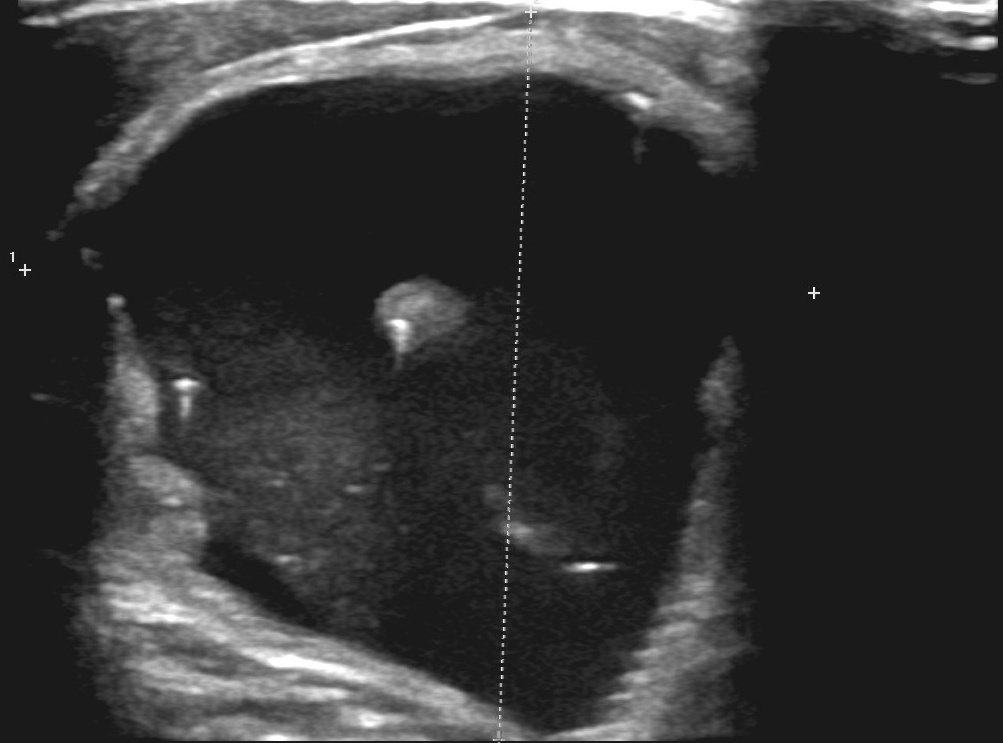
Still image from a thyroid ultrasound examination.
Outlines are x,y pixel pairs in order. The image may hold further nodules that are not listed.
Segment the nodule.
[126,128,57,196,47,292,97,504,194,609,263,648,547,727,647,667,753,564,805,443,809,267,788,193,692,92,528,53,234,84]
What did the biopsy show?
Benign.